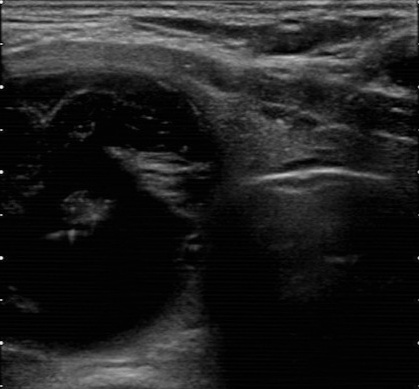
B-mode thyroid ultrasound.
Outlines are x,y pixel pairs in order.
Biopsy-proven benign nodule at [9,72,0,80,0,340,4,348,46,354,126,348,179,312,205,267,213,225,211,125,184,88,141,69].